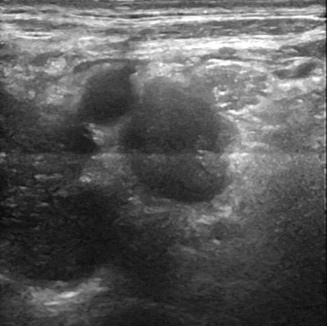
Thyroid sonogram, B-mode.
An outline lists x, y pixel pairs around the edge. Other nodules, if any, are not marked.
nodule: [0, 39, 0, 279, 32, 298, 97, 290, 183, 301, 227, 260, 260, 163, 309, 159, 326, 143, 327, 78, 299, 43, 156, 47, 79, 33]
biopsy: benign